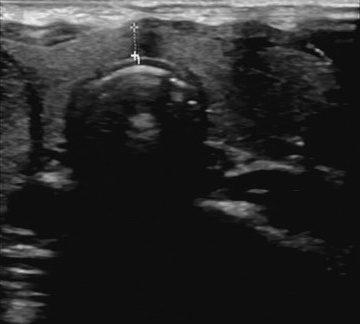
Thyroid sonogram, B-mode.
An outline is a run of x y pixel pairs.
Malignant nodule (needle biopsy): 162 20 153 15 148 15 142 19 130 24 121 35 122 48 120 58 133 60 161 61 167 52 168 31.